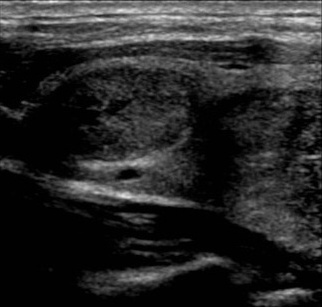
B-mode ultrasound of the thyroid.
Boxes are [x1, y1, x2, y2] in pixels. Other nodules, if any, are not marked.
Thyroid nodule: [19, 67, 209, 183]. It spans about three fifths of the image width. Biopsy result: benign.